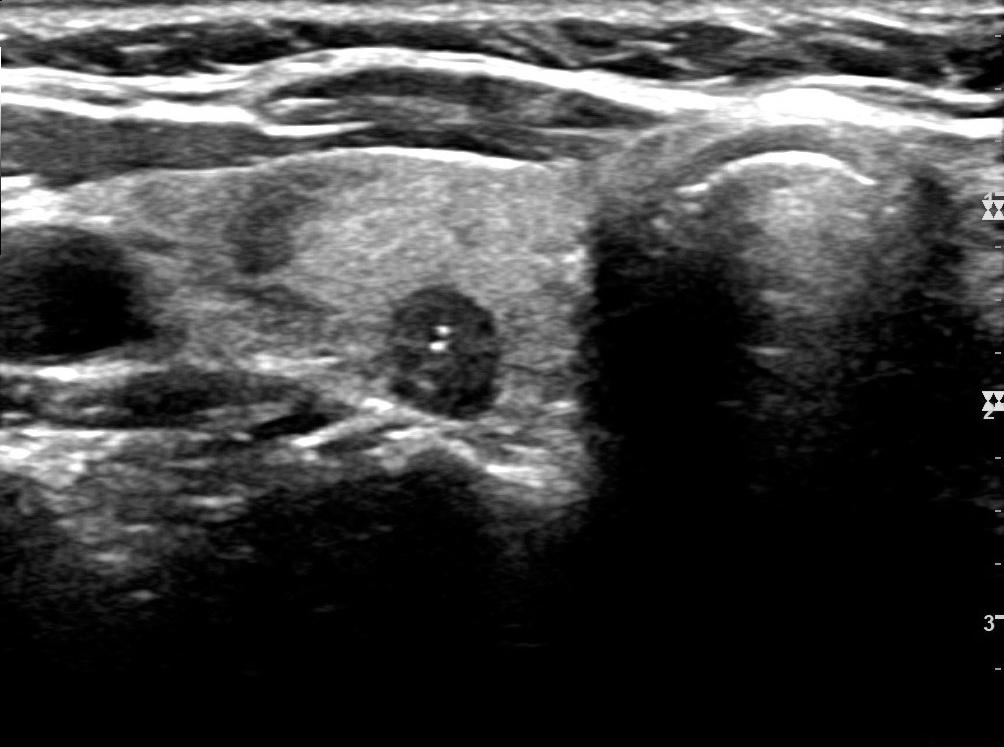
Neck ultrasound showing the thyroid, grey scale.
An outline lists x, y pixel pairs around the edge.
Biopsy-proven malignant nodule at [405, 290, 385, 303, 388, 400, 433, 419, 468, 420, 494, 409, 504, 385, 504, 325, 458, 282]. It spans about an eighth of the image width.